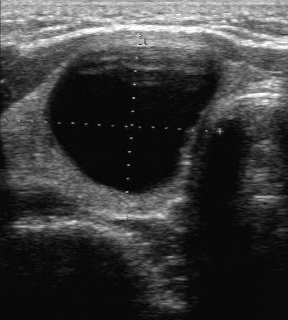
Neck ultrasound showing the thyroid, grey scale.
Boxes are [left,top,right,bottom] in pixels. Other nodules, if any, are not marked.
Thyroid nodule: [45,35,233,196]. Needle biopsy: benign.